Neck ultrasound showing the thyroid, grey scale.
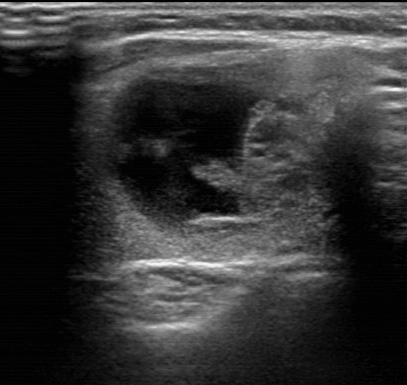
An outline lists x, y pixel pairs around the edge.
Benign nodule (needle biopsy): [123, 94, 111, 148, 115, 178, 123, 201, 156, 229, 225, 232, 281, 223, 315, 195, 320, 130, 304, 100, 286, 83, 238, 74, 162, 73, 139, 79].